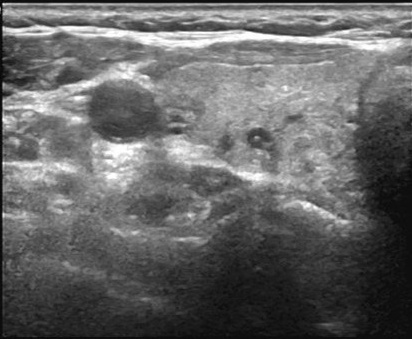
Grey-scale thyroid ultrasound image.
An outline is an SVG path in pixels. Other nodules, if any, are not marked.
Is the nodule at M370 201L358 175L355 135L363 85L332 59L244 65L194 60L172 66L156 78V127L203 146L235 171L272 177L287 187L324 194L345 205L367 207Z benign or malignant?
Benign.